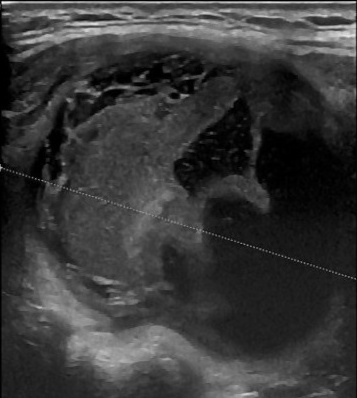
Neck ultrasound showing the thyroid, grey scale.
The image carries calipers.
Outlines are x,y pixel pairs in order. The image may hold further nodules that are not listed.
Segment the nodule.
[118,57,61,105,30,162,33,233,62,290,111,326,170,331,234,370,267,370,300,354,336,322,353,286,355,162,335,110,288,75,192,51]
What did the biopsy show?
It was benign on biopsy.